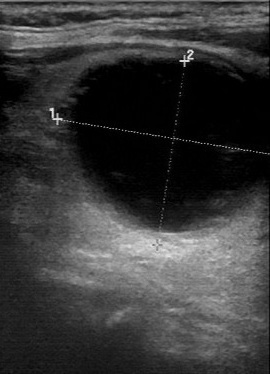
Neck ultrasound showing the thyroid, grey scale.
Calipers are visible.
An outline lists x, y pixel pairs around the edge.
The nodule is at [94, 60, 75, 73, 57, 99, 55, 138, 94, 202, 148, 244, 169, 249, 205, 235, 242, 208, 266, 180, 270, 132, 234, 83, 202, 62, 171, 53]. Biopsy result: benign.